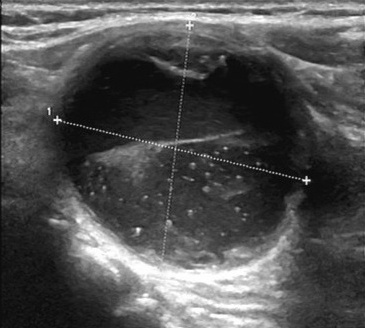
Still image from a thyroid ultrasound examination.
Calipers have been placed.
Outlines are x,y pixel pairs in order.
Benign nodule (needle biopsy): [97,36,71,61,54,93,57,156,82,202,131,250,176,268,230,268,267,252,290,222,308,147,308,113,282,63,232,27,187,18,138,21]. Its width is about two thirds of the image's.